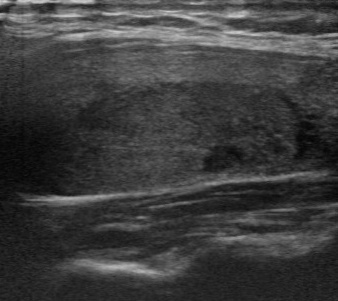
Grey-scale thyroid ultrasound image.
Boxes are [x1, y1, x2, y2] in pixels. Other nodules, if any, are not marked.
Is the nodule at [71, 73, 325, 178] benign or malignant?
Benign.